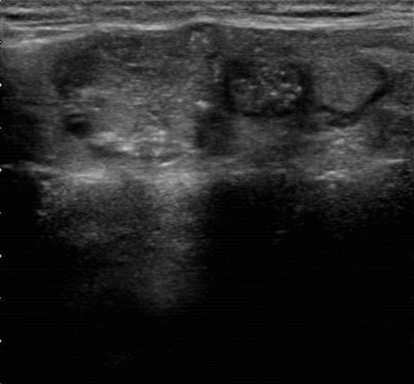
Neck ultrasound showing the thyroid, grey scale.
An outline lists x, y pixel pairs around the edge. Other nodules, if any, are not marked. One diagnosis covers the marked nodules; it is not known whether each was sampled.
{"nodules": [{"outline": [220, 32, 206, 23, 196, 23, 152, 43, 114, 32, 85, 36, 55, 53, 47, 69, 54, 117, 68, 137, 105, 156, 155, 162, 180, 155, 199, 140, 212, 115, 222, 65]}, {"outline": [301, 52, 273, 40, 233, 53, 225, 60, 223, 68, 226, 104, 250, 120, 279, 123, 301, 117, 311, 96, 310, 78]}], "recorded_diagnosis": "malignant"}